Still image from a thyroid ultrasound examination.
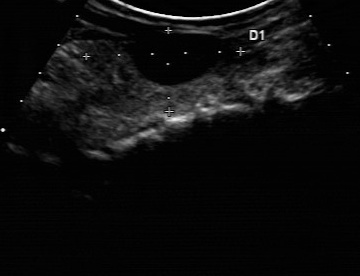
Calipers have been placed.
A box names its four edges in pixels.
Thyroid nodule: left=119, top=24, right=267, bottom=86. Benign on needle biopsy.